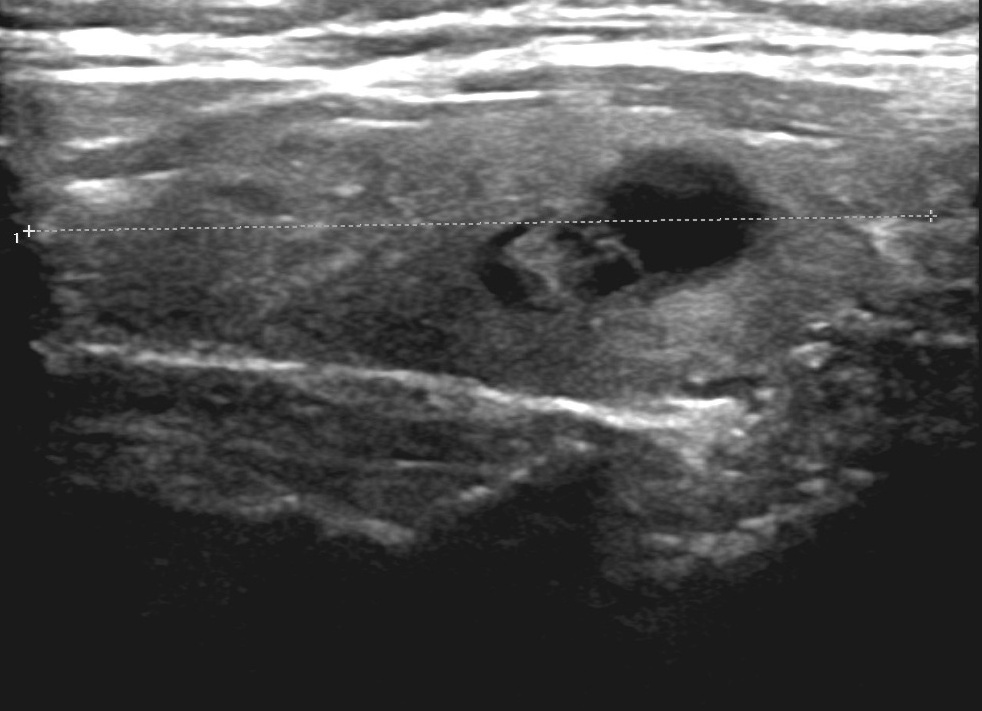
B-mode ultrasound of the thyroid.
Calipers are visible.
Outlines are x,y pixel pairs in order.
Thyroid nodule: [762,211,745,175,702,154,655,150,580,166,525,203,497,233,483,258,485,296,530,314,689,291,756,256]. It spans about a quarter of the image width. Cytology from needle biopsy was malignant.